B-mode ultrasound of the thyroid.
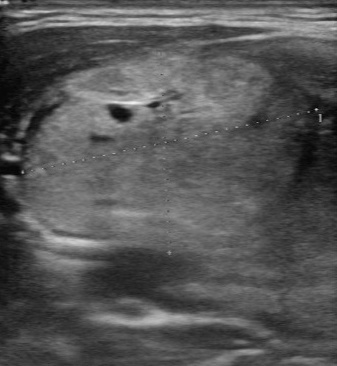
Calipers have been placed.
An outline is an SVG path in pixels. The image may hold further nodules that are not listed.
Benign nodule (needle biopsy): M305 99L271 68L241 55L140 54L69 72L42 92L18 162L22 195L36 221L60 235L166 246L228 238L258 222L298 181L314 125Z.